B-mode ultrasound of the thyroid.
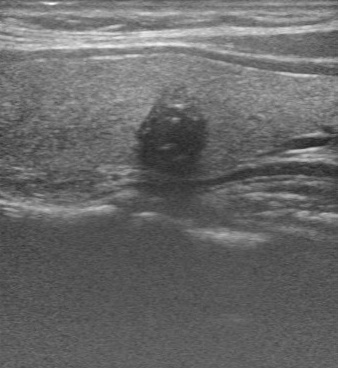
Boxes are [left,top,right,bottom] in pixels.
Biopsy-proven malignant nodule at [136,83,212,157].